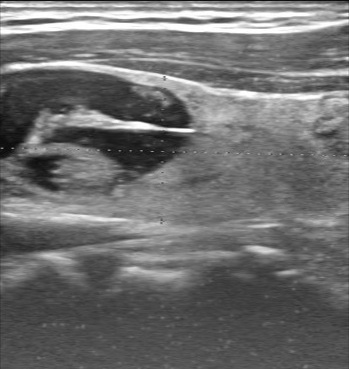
B-mode ultrasound of the thyroid.
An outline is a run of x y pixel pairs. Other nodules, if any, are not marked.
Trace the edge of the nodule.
0 74 0 190 33 202 81 209 115 201 173 166 206 132 205 119 185 100 141 80 67 66 14 66
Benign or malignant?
Benign.